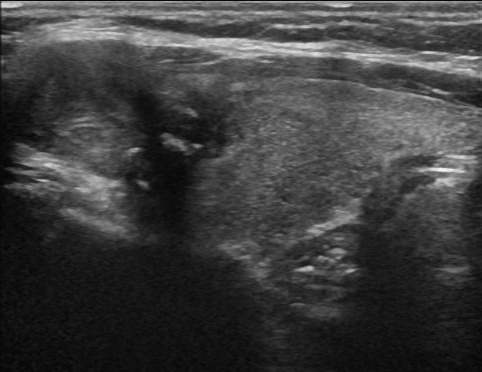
Still image from a thyroid ultrasound examination.
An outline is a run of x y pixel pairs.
Findings: Thyroid nodule: 232 101 205 87 174 89 147 103 140 131 153 151 202 163 226 150 241 123.
Cytology: malignant.